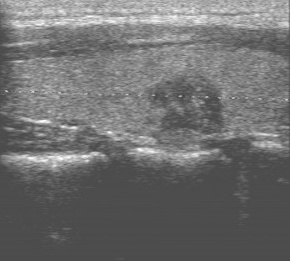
Neck ultrasound showing the thyroid, grey scale.
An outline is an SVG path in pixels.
Nodule: M196 70H181L166 77L144 81L140 93L147 107L142 124L149 138L167 149L206 141L226 128L227 101L224 88Z
Biopsy result: malignant